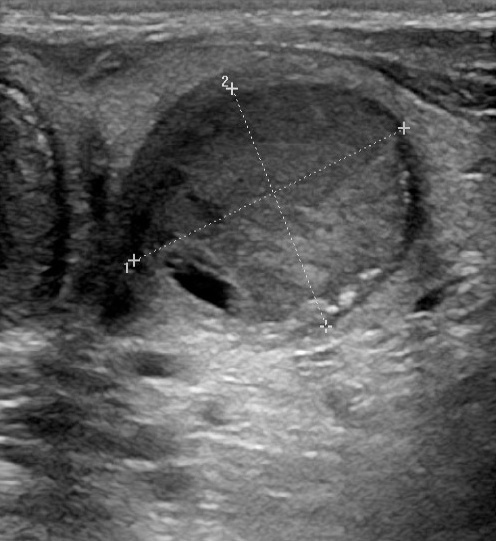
B-mode thyroid ultrasound.
Calipers are visible.
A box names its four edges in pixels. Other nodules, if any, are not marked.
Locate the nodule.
left=95, top=65, right=428, bottom=350
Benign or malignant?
Malignant.